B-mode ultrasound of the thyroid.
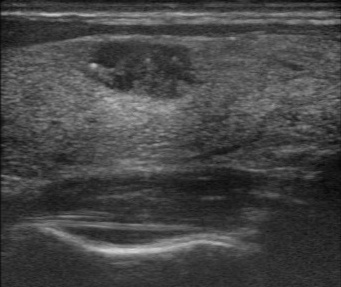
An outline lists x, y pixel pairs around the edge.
A thyroid nodule, malignant on biopsy, at [86, 63, 86, 73, 119, 95, 162, 102, 182, 100, 201, 89, 206, 83, 198, 77, 194, 68, 194, 55, 188, 46, 150, 39, 118, 37, 96, 41].